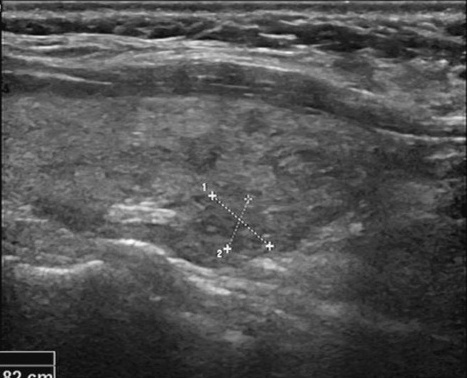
Thyroid sonogram, B-mode.
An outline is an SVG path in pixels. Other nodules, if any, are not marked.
The nodule is at M214 195L209 203L208 220L210 233L215 241L225 251L246 256L259 255L268 252L274 245L275 232L266 211L255 200L240 193L223 192Z. Benign on needle biopsy.